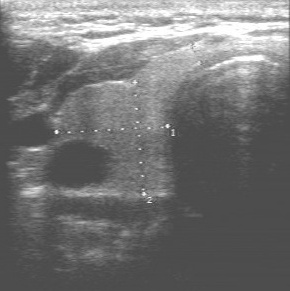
Still image from a thyroid ultrasound examination.
Calipers are visible.
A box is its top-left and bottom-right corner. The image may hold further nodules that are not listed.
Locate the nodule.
(42, 139), (113, 192)
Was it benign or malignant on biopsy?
Biopsy result: malignant.